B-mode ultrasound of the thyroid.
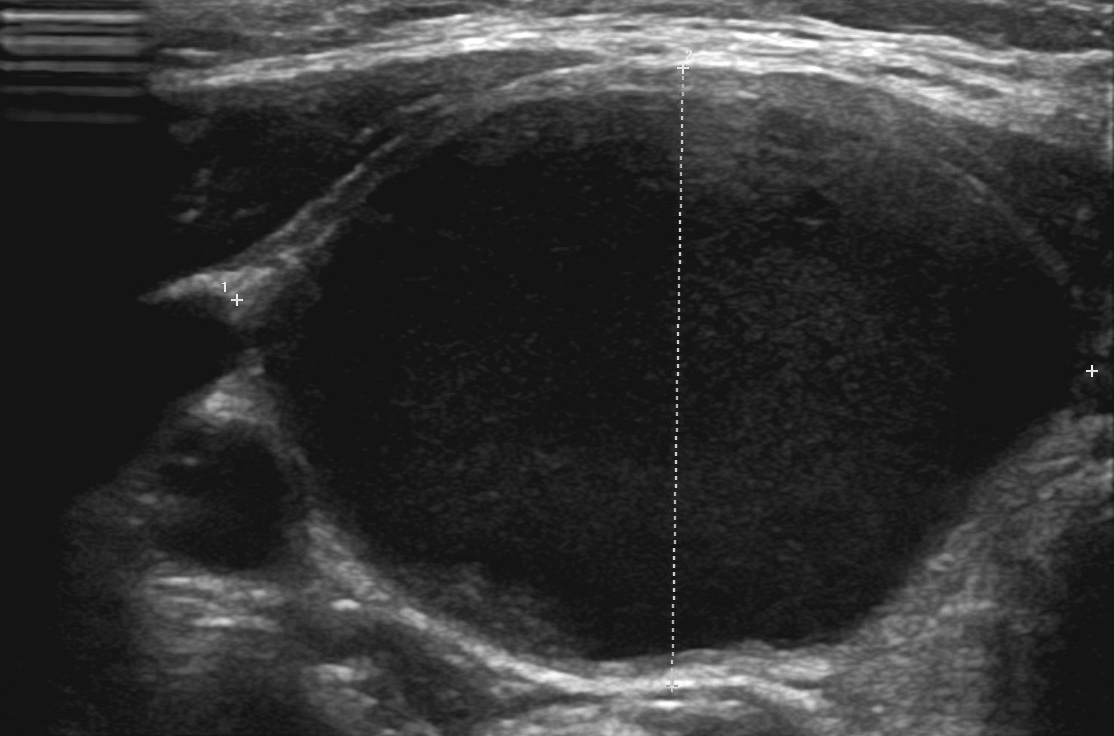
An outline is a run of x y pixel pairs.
A thyroid nodule, benign on biopsy, at 269 264 264 413 318 528 416 611 605 676 839 646 1062 440 1086 389 1078 297 1031 209 971 139 879 99 551 79 395 140.